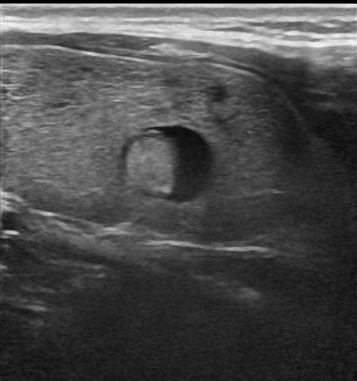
Still image from a thyroid ultrasound examination.
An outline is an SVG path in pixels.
Nodule: M128 137L120 148L116 162L127 184L144 195L182 202L195 200L212 187L218 153L200 129L183 123L162 124L146 128Z
Biopsy result: malignant